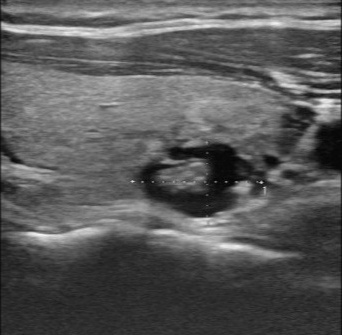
Grey-scale thyroid ultrasound image.
Calipers are visible.
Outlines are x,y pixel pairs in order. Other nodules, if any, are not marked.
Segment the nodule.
[263,182,262,175,238,151,218,144,204,144,169,149,150,160,139,173,137,191,155,205,187,215,207,215,246,201,258,193]
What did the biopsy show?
Needle biopsy: benign.